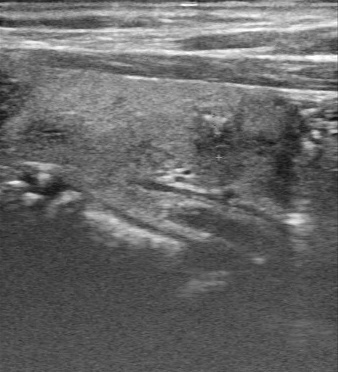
Still image from a thyroid ultrasound examination.
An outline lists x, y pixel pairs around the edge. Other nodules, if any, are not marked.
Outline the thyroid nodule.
[184, 99, 185, 144, 201, 161, 268, 161, 283, 172, 298, 172, 312, 166, 338, 134, 337, 97, 308, 96, 266, 85, 228, 85]
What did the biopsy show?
Benign.